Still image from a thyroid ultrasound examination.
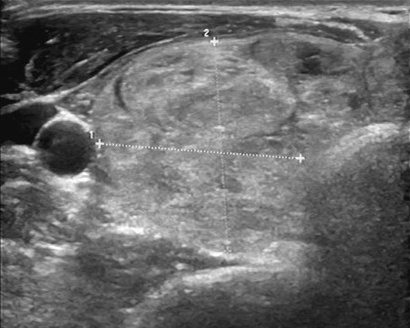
The image carries calipers.
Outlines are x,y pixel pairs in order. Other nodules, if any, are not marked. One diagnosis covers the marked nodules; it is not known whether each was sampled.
Finding: One lobed outline is marked, which may hold touching nodules: [410,30,366,63,335,45,293,34,261,37,247,53,214,41,176,45,118,72,114,99,125,117,201,144,259,138,277,147,298,146,300,96,359,118,410,125].
Diagnosis on record: benign, recorded for the image as a whole.